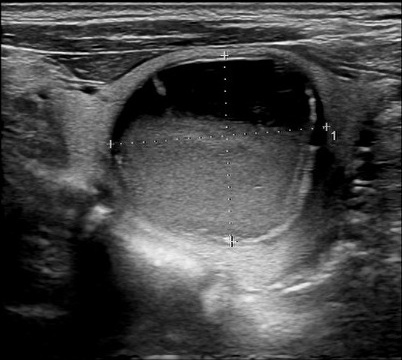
B-mode ultrasound of the thyroid.
Calipers have been placed.
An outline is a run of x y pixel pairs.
Biopsy-proven benign nodule at 295 60 269 53 196 55 144 74 110 125 109 162 123 197 154 224 193 240 248 244 282 233 305 209 329 122 317 80.